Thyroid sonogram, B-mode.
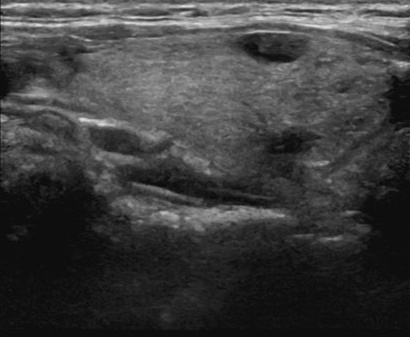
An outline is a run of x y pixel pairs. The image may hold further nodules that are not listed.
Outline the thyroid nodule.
225 37 231 47 261 64 268 65 292 64 302 59 311 50 313 42 309 35 291 32 242 32
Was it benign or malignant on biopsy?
Benign.